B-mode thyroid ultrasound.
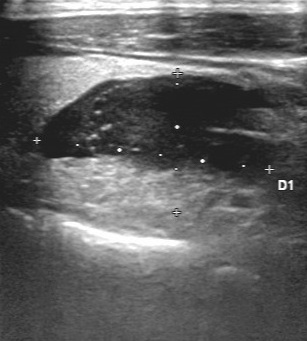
Calipers are visible.
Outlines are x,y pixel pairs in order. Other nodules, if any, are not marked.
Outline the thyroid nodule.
[277,128,273,106,258,91,210,76,173,72,122,76,92,86,47,121,36,143,40,155,99,155,187,171,256,176,275,149]
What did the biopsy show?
Benign.